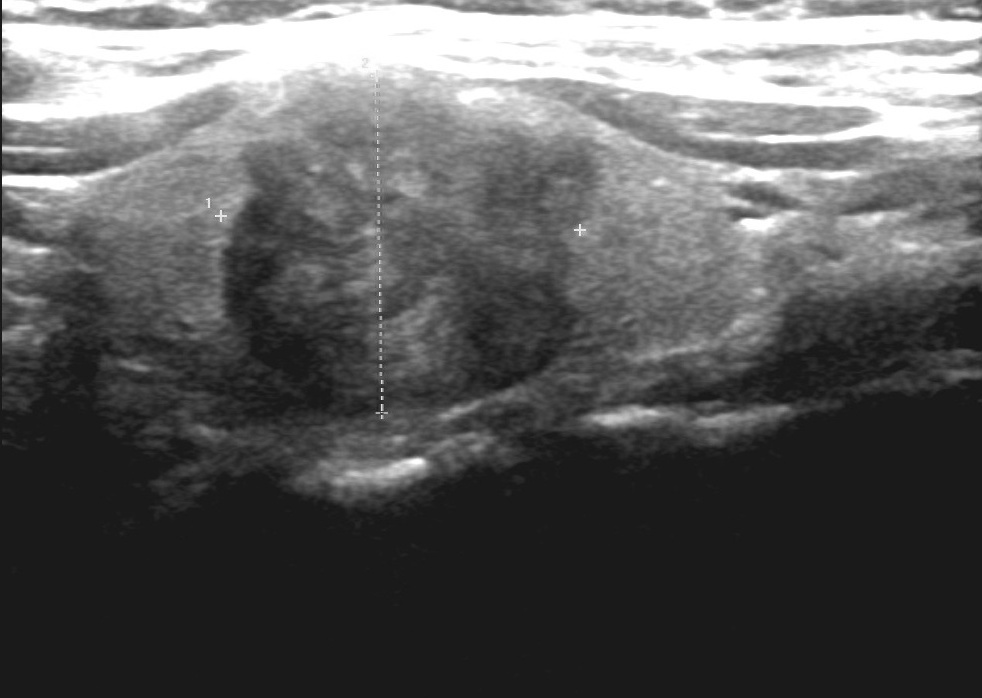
B-mode thyroid ultrasound.
Calipers have been placed.
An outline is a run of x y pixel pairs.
Malignant nodule (needle biopsy): 237 125 208 246 210 287 242 363 303 412 346 428 459 413 527 388 580 320 595 190 581 134 555 115 480 87 333 76. It spans about two fifths of the image width.